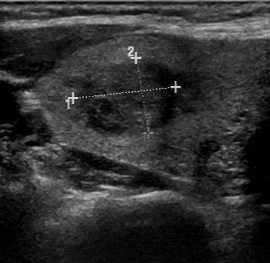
Neck ultrasound showing the thyroid, grey scale.
Calipers are visible.
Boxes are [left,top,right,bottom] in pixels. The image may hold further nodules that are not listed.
nodule: [66,55,191,139]
biopsy: benign